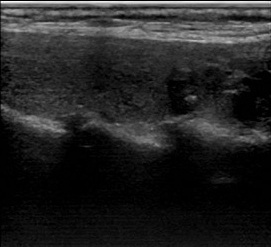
Thyroid sonogram, B-mode.
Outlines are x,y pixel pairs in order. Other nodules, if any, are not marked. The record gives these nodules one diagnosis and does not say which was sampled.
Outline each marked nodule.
A lobed area that may be several touching nodules is marked at [162,72,159,91,163,107,181,116,194,114,201,103,219,103,224,117,236,129,256,131,271,110,266,91,252,75,250,79,244,75,223,74,207,66,179,72].
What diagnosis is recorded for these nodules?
The diagnosis recorded for this image is malignant.